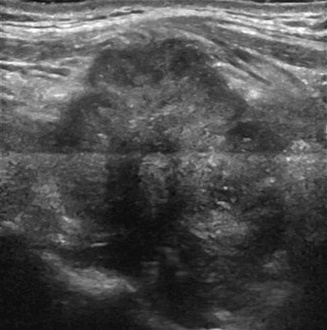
B-mode ultrasound of the thyroid.
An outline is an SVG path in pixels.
Thyroid nodule: M118 33L97 47L49 124L41 237L69 271L185 330H227L276 301L326 232L327 107L296 70L249 45L183 26Z.